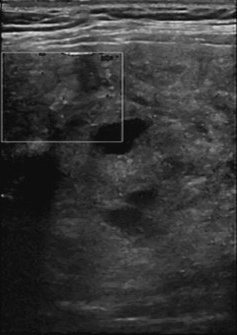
Thyroid ultrasound.
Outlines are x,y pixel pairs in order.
Thyroid nodule: [114,110,96,119,86,136,83,148,84,210,91,227,108,242,123,248,139,248,154,244,174,223,193,183,193,155,186,135,166,117,149,112]. Needle biopsy: benign.